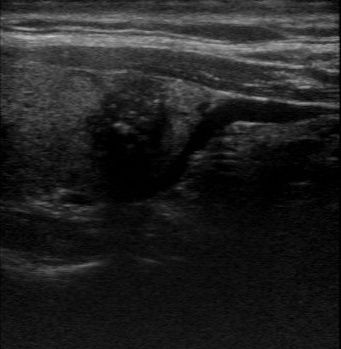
B-mode thyroid ultrasound.
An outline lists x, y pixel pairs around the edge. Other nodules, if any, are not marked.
{"nodules": [{"outline": [161, 96, 140, 84, 109, 88, 98, 93, 97, 103, 86, 114, 83, 122, 88, 151, 99, 163, 112, 165, 146, 164, 159, 151, 166, 130, 167, 108]}], "biopsy": "malignant"}